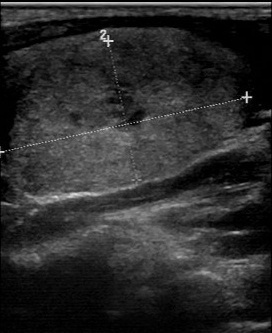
Neck ultrasound showing the thyroid, grey scale.
The image carries calipers.
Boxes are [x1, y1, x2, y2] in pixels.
Location: [0, 30, 248, 197]
Cytology: malignant